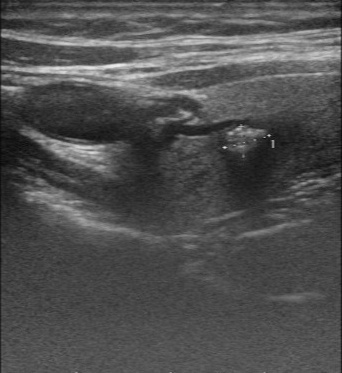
Thyroid sonogram, B-mode.
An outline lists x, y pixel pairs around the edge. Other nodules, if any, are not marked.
{"nodules": [{"outline": [269, 133, 265, 127, 248, 123, 239, 123, 220, 133, 217, 143, 219, 153, 228, 156, 246, 156, 255, 151, 269, 137]}], "recorded_diagnosis": "malignant"}